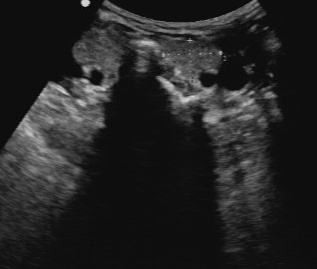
B-mode ultrasound of the thyroid.
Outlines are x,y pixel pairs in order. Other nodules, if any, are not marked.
A nodule is marked at [205,34,194,34,188,32,173,38,166,39,161,43,157,53,157,61,162,73,184,97,211,87,219,74,221,48,215,39]. Biopsy result: benign.